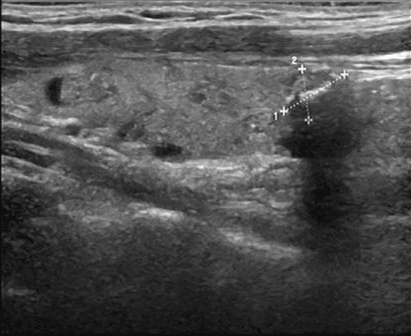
Still image from a thyroid ultrasound examination.
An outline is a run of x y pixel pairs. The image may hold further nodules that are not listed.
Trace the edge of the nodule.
346 74 331 67 314 65 301 71 293 77 285 94 282 111 293 119 302 123 321 114 341 89
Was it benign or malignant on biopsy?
It was malignant on biopsy.